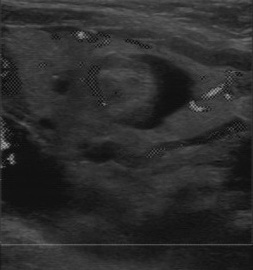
Ultrasound image of the thyroid gland.
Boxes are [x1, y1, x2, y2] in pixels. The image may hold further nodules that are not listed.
A thyroid nodule, malignant on biopsy, at [32, 49, 240, 174].